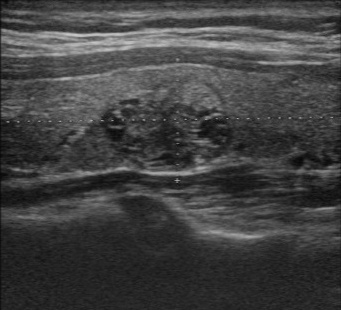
Still image from a thyroid ultrasound examination.
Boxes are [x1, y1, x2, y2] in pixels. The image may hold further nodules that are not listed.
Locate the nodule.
[106, 78, 229, 169]
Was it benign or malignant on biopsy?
Cytology from needle biopsy was benign.